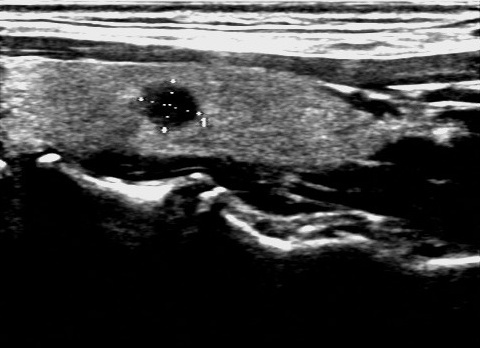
Grey-scale thyroid ultrasound image.
Calipers are visible.
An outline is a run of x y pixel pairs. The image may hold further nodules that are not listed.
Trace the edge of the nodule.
128 98 130 110 147 119 155 130 156 137 164 140 170 134 176 131 184 131 196 126 203 121 205 114 205 105 199 93 189 82 179 79 150 79 142 83 136 95
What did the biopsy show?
Malignant.